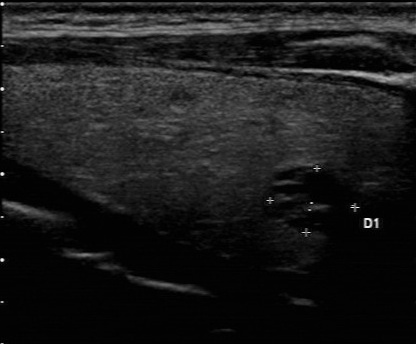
B-mode thyroid ultrasound.
Calipers have been placed.
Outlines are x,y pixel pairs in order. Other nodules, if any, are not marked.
Findings: A focal thyroid nodule is seen at [273,166,272,178,260,204,271,223,280,222,288,229,312,233,325,229,347,215,353,201,354,187,329,161,318,163,312,160,296,160]. It spans about a quarter of the image width.
Cytology: benign.